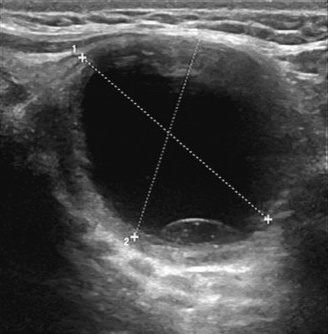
B-mode ultrasound of the thyroid.
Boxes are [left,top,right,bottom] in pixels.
Location: [61,33,303,261]
Cytology: benign